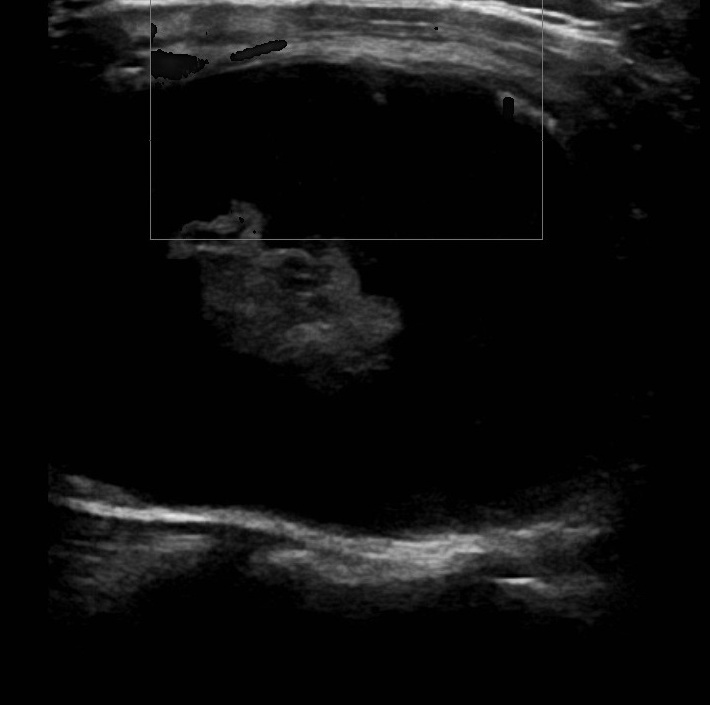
Thyroid ultrasound.
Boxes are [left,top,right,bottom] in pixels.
A thyroid nodule, benign on biopsy, at [29,51,682,540].